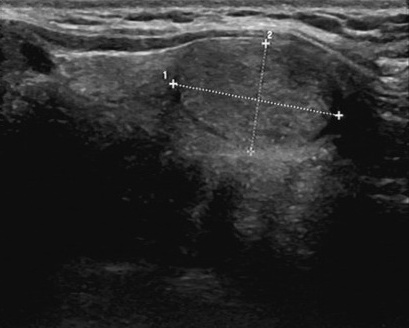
Still image from a thyroid ultrasound examination.
Calipers have been placed.
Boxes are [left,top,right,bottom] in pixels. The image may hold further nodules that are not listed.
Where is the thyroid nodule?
[173,42,333,147]
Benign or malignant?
Benign.